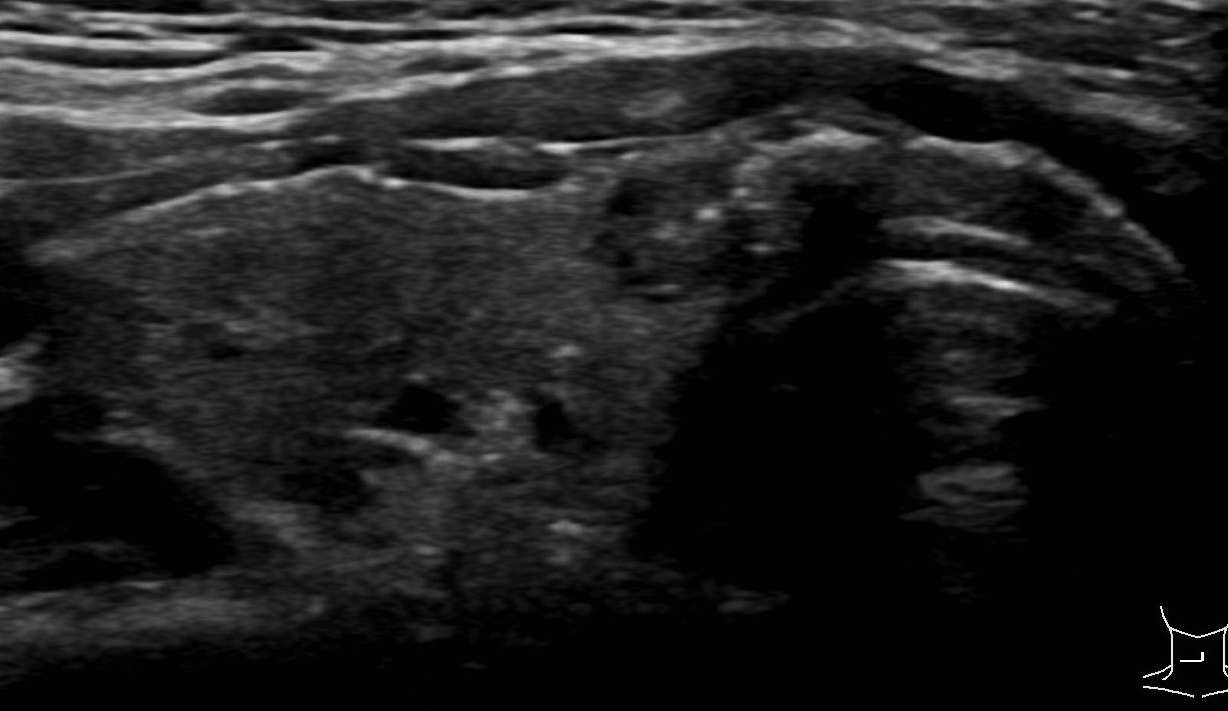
Still image from a thyroid ultrasound examination.
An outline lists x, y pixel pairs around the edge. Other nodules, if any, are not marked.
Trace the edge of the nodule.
[784, 170, 763, 150, 744, 143, 713, 143, 671, 161, 648, 157, 627, 164, 590, 206, 590, 252, 612, 281, 645, 296, 706, 299, 764, 287, 796, 219]
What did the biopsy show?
It was malignant on biopsy.